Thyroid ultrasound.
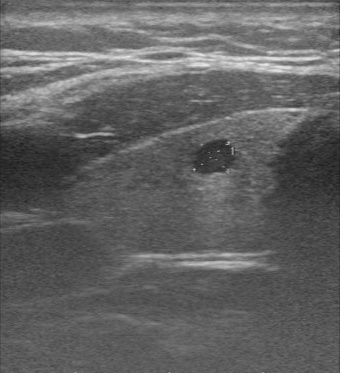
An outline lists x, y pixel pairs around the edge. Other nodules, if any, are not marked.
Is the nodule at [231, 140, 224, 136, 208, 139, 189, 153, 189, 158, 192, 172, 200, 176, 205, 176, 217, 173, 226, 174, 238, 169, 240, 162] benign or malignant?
Biopsy result: malignant.